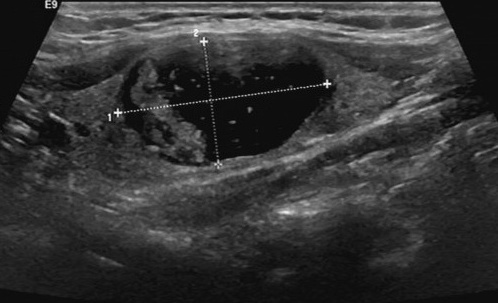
Grey-scale thyroid ultrasound image.
The image carries calipers.
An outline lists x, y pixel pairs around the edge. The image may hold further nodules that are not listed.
Nodule: [333, 82, 318, 47, 298, 37, 197, 37, 174, 41, 138, 58, 122, 78, 115, 113, 132, 140, 173, 165, 219, 162, 284, 147, 318, 121, 332, 102]
Biopsy result: benign